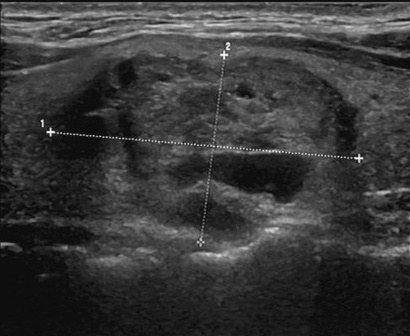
B-mode thyroid ultrasound.
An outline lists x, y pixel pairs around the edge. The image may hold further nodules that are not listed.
{"nodules": [{"outline": [355, 109, 310, 71, 224, 48, 139, 54, 95, 75, 50, 124, 44, 194, 54, 213, 162, 246, 230, 246, 274, 229, 317, 230, 335, 223, 360, 189, 364, 152]}], "biopsy": "benign"}